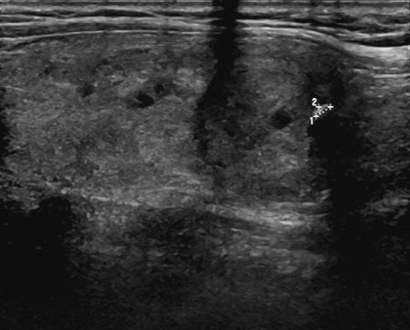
Thyroid sonogram, B-mode.
The image carries calipers.
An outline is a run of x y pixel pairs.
Nodule: 204 78 189 130 197 173 223 199 323 209 377 186 380 107 351 71 308 47 235 44
Biopsy result: benign